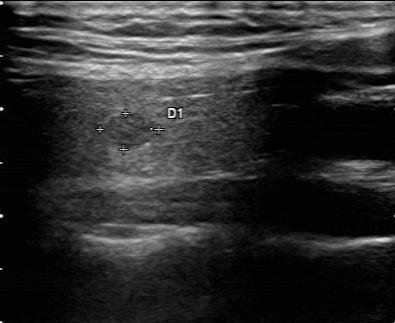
B-mode thyroid ultrasound.
Calipers are visible.
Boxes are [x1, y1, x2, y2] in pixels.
A thyroid nodule, benign on biopsy, at [102, 109, 158, 150].